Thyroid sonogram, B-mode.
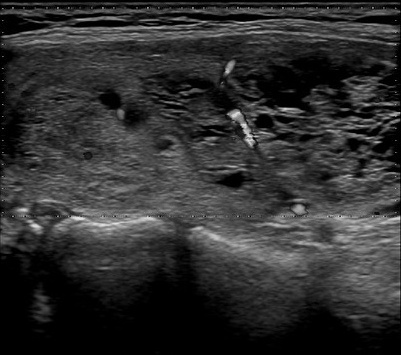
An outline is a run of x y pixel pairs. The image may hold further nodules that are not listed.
Nodule: 401 69 338 52 165 71 108 63 43 68 15 91 2 150 26 183 87 205 161 201 196 182 284 222 377 217 401 200
Biopsy result: benign